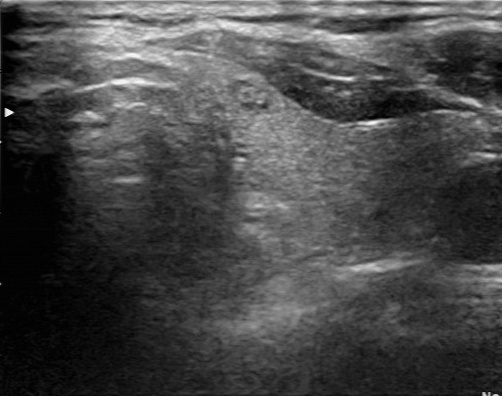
B-mode thyroid ultrasound.
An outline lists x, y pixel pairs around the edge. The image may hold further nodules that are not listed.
{"nodules": [{"outline": [234, 75, 226, 83, 224, 90, 225, 97, 231, 108, 240, 113, 253, 117, 262, 117, 266, 115, 275, 103, 276, 87, 262, 75, 256, 72, 241, 72]}], "recorded_diagnosis": "malignant"}